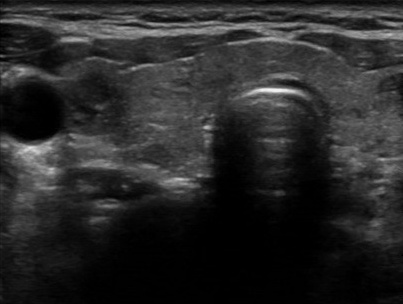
Neck ultrasound showing the thyroid, grey scale.
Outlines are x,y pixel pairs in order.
Findings: The nodule is at [63,89,62,102,67,129,85,137,96,135,103,141,122,149,149,140,154,132,149,124,138,117,135,110,134,95,129,89,99,69,88,68,72,79].
Cytology: benign.